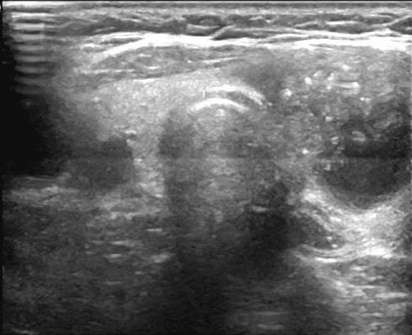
Neck ultrasound showing the thyroid, grey scale.
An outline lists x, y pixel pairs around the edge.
Ultrasound: Thyroid nodule: [290, 66, 279, 84, 278, 115, 313, 184, 346, 210, 374, 209, 403, 199, 411, 184, 412, 107, 401, 80, 380, 64, 334, 53, 314, 53].
Biopsy: malignant.